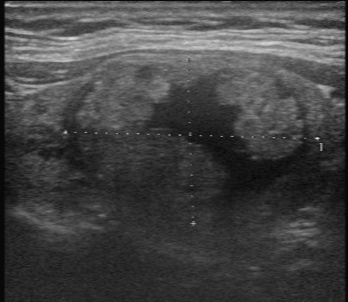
Still image from a thyroid ultrasound examination.
Calipers are visible.
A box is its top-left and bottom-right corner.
Ultrasound: Thyroid nodule: (71, 54), (313, 228).
Biopsy: benign.